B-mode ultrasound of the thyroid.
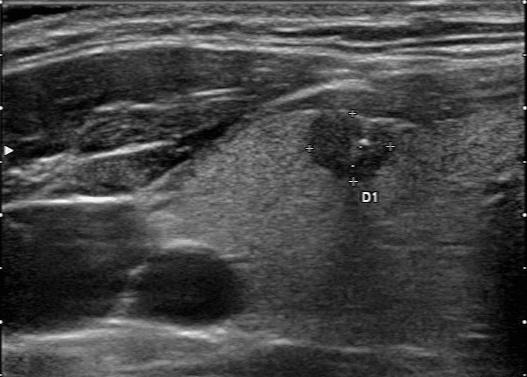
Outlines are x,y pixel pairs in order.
Ultrasound: The nodule is at [321,112,310,124,304,136,310,161,337,177,347,177,357,181,367,181,379,173,396,147,392,136,385,127,332,108].
Biopsy: malignant.